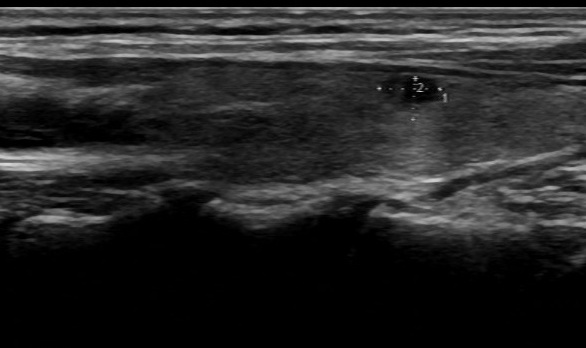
B-mode ultrasound of the thyroid.
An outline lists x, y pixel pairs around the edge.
Finding: There is a thyroid nodule at [380, 91, 384, 98, 414, 107, 432, 103, 442, 97, 442, 84, 431, 77, 423, 75, 404, 75, 390, 77, 381, 81]. It spans about a tenth of the image width.
Diagnosis on record: benign.